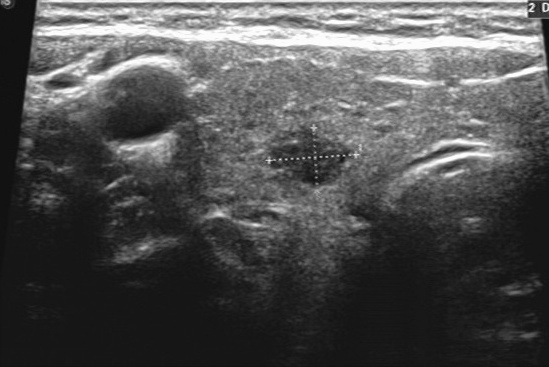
Thyroid sonogram, B-mode.
Calipers are visible.
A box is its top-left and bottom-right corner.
Findings: Thyroid nodule: (264, 117), (356, 191).
Cytology: malignant.